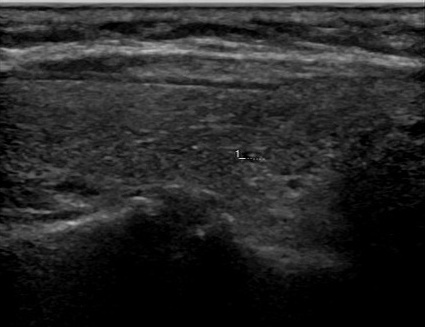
Thyroid sonogram, B-mode.
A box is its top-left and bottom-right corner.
nodule: (235, 149), (268, 161)
diagnosis: benign